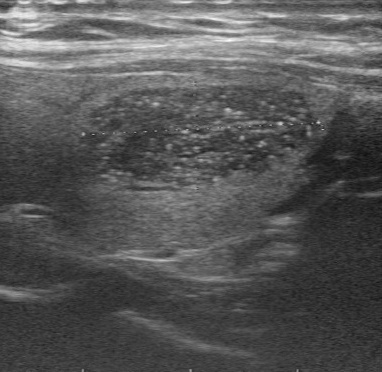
Still image from a thyroid ultrasound examination.
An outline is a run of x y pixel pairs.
The nodule is at 79 136 83 155 124 188 195 192 258 173 287 157 314 130 317 106 308 93 297 89 173 81 110 96 89 112. It was benign on biopsy.